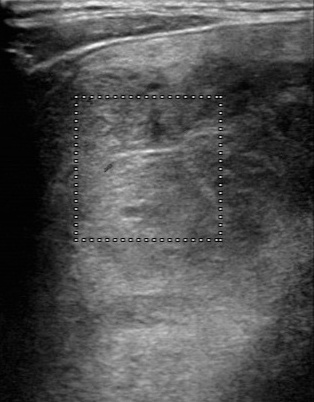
Still image from a thyroid ultrasound examination.
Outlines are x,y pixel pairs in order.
Benign nodule (needle biopsy): [269,67,259,58,205,52,164,67,100,66,79,75,75,88,83,107,113,145,135,152,157,151,195,131,261,113,267,101].